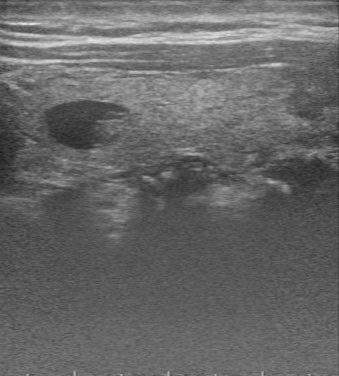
Grey-scale thyroid ultrasound image.
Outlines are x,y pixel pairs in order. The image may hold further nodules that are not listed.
A thyroid nodule, malignant on biopsy, at [38,122,41,137,77,154,89,155,94,151,117,148,128,141,140,130,145,116,121,102,100,102,82,96,63,99,41,109].